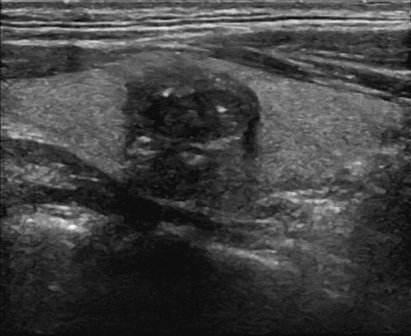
Still image from a thyroid ultrasound examination.
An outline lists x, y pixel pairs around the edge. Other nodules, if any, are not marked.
{"nodules": [{"outline": [130, 78, 118, 135, 120, 167, 146, 187, 179, 203, 216, 209, 250, 202, 259, 165, 262, 118, 254, 90, 227, 73, 198, 67, 160, 69]}], "biopsy": "malignant"}